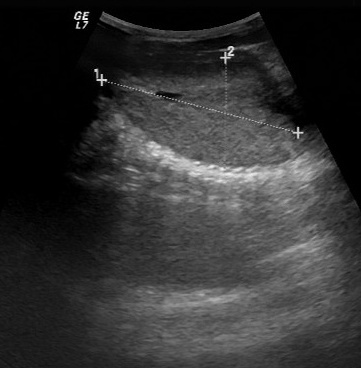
B-mode ultrasound of the thyroid.
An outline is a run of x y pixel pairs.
There is a thyroid nodule at 101 73 99 87 123 122 193 163 215 170 257 173 296 160 306 147 305 119 271 67 248 48 148 50 116 60. Its width is about three fifths of the image's. Benign on needle biopsy.